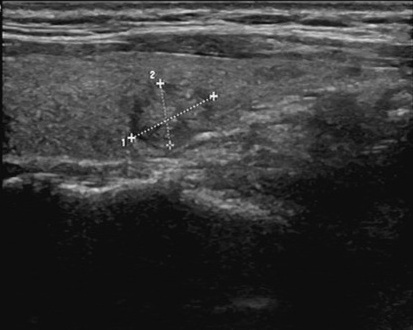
Thyroid sonogram, B-mode.
The image carries calipers.
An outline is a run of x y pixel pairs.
There is a thyroid nodule at 142 92 137 102 134 127 144 140 158 147 187 146 197 141 209 127 211 110 206 95 195 90 170 86 154 86. Cytology from needle biopsy was benign.